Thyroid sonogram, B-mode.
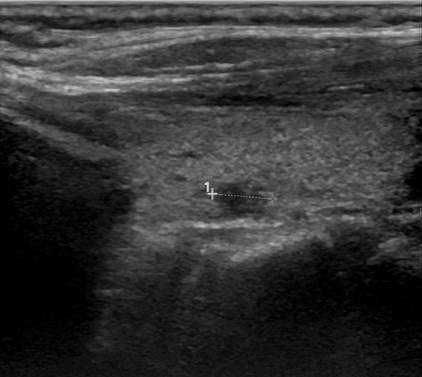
Calipers are visible.
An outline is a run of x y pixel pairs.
Nodule: 210 196 220 211 237 215 256 216 267 213 275 206 275 198 267 189 237 179 220 180 214 183
Biopsy result: benign